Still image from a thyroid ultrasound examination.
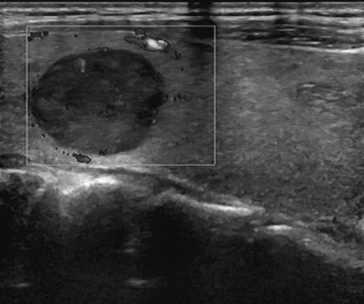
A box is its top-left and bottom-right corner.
Finding: The nodule is at (26, 49), (161, 153). Its width is about two fifths of the image's.
Biopsy outcome: benign.